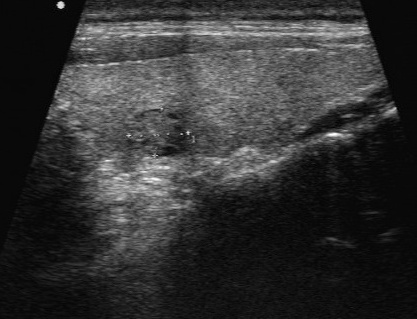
Still image from a thyroid ultrasound examination.
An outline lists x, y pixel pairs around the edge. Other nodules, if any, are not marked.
{"nodules": [{"outline": [117, 128, 117, 138, 124, 149, 137, 158, 157, 159, 173, 157, 185, 152, 190, 141, 188, 125, 177, 114, 165, 111, 143, 111, 127, 116]}], "biopsy": "benign"}